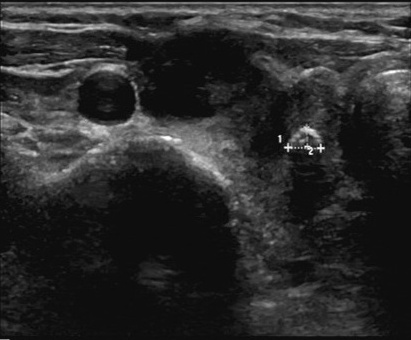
Neck ultrasound showing the thyroid, grey scale.
Calipers are visible.
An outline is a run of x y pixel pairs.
Nodule: 327 148 319 131 307 124 298 127 289 136 282 153 292 156 313 157 322 155
Recorded diagnosis: malignant